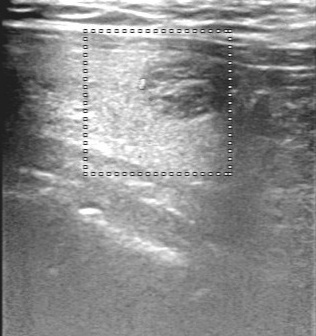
Still image from a thyroid ultrasound examination.
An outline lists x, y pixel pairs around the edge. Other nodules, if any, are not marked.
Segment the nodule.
[141, 62, 143, 84, 149, 106, 164, 119, 192, 120, 218, 113, 232, 95, 235, 84, 234, 73, 224, 63, 211, 57, 169, 50, 153, 52]
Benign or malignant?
Cytology from needle biopsy was benign.